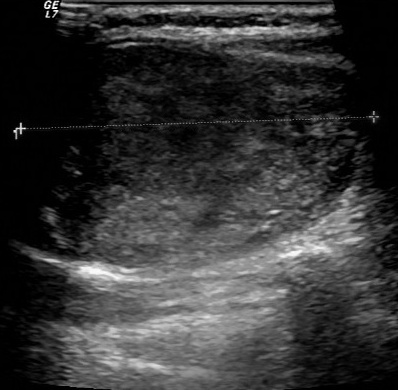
Neck ultrasound showing the thyroid, grey scale.
Calipers have been placed.
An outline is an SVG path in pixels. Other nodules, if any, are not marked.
Nodule: M11 53L12 236L34 252L126 270H208L283 244L355 191V118L340 92L313 77L148 44Z
Biopsy result: benign